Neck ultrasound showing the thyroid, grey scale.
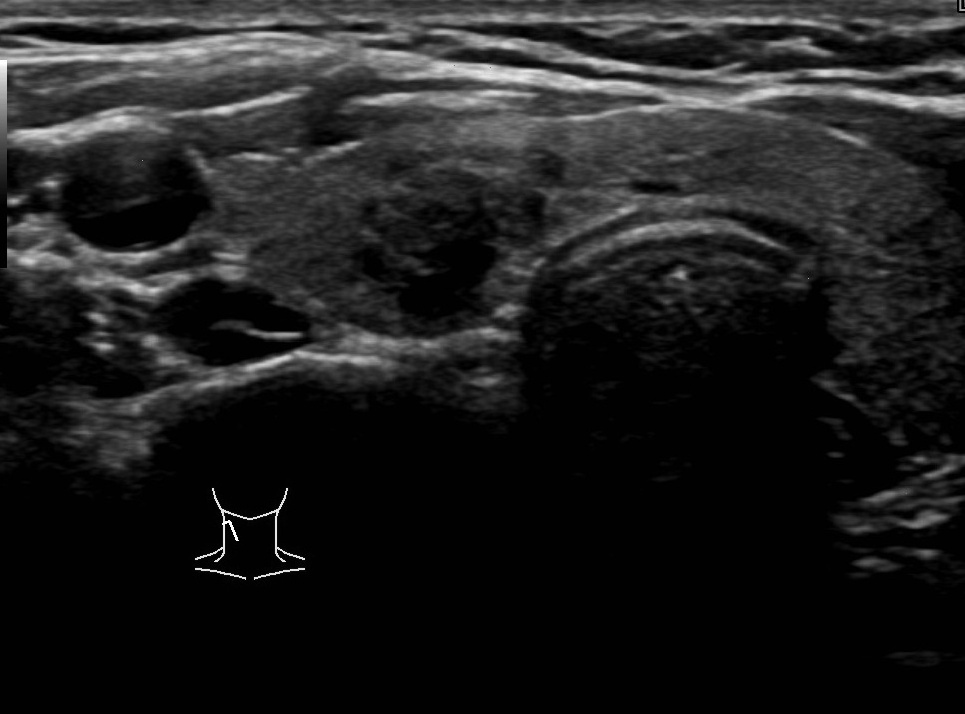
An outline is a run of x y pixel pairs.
The nodule is at 567 156 525 141 403 149 364 187 353 223 351 265 364 293 408 336 435 339 485 325 516 328 541 263 548 193. Its width is about a quarter of the image's. Cytology from needle biopsy was benign.